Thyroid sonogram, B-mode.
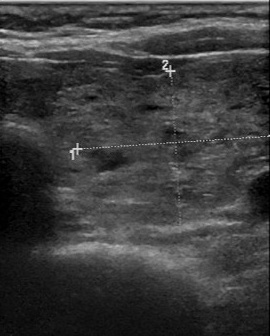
Calipers have been placed.
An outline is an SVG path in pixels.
A thyroid nodule, benign on biopsy, at M270 55L213 52L159 77L79 83L55 93L39 126L91 227L116 235L197 233L237 209L270 167Z.